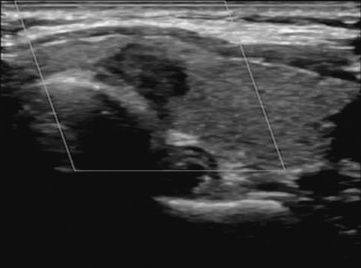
Thyroid ultrasound.
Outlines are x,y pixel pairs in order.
Benign nodule (needle biopsy): [102,52,98,56,96,64,142,98,153,117,167,124,176,117,184,105,190,83,190,60,184,52,168,43,148,37,124,40].